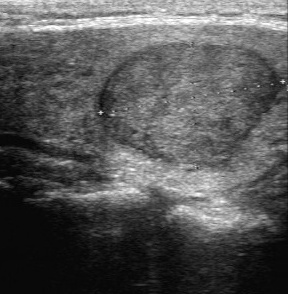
B-mode thyroid ultrasound.
Calipers have been placed.
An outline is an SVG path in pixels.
Finding: A focal thyroid nodule is seen at M102 68L91 108L104 134L147 160L187 174L223 175L242 169L256 128L288 97V71L284 61L240 44L184 38L151 41Z. It spans about two thirds of the image width.
Biopsy outcome: benign.